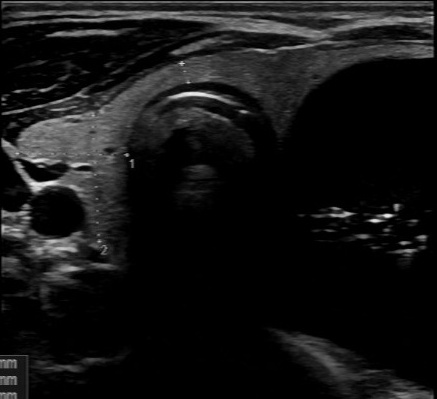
Grey-scale thyroid ultrasound image.
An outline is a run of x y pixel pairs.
There is a thyroid nodule at 393 54 322 78 294 111 286 147 299 197 327 234 368 259 408 266 423 262 431 241 426 206 429 102 420 58. Cytology from needle biopsy was benign.